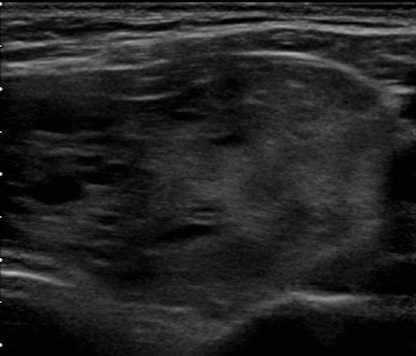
B-mode ultrasound of the thyroid.
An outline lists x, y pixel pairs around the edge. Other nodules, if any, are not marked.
{"nodules": [{"outline": [398, 113, 370, 83, 310, 62, 249, 63, 155, 95, 0, 86, 0, 273, 38, 277, 106, 308, 233, 320, 373, 243]}], "biopsy": "benign"}